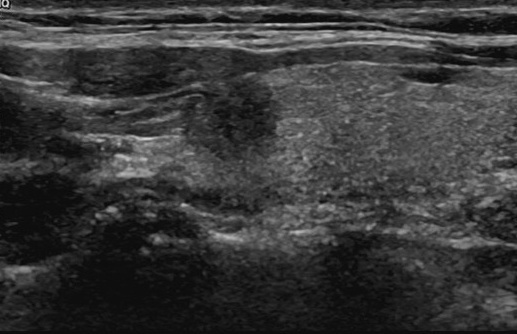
Neck ultrasound showing the thyroid, grey scale.
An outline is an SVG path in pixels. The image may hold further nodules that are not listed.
A nodule is marked at M254 70L200 81L190 86L183 96L176 127L169 131L177 135L189 151L203 162L254 168L271 161L280 150L278 132L285 116L283 105L271 97L269 83Z. Cytology from needle biopsy was malignant.